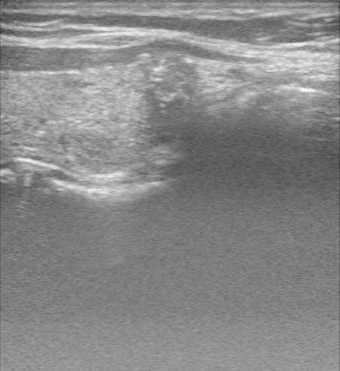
B-mode ultrasound of the thyroid.
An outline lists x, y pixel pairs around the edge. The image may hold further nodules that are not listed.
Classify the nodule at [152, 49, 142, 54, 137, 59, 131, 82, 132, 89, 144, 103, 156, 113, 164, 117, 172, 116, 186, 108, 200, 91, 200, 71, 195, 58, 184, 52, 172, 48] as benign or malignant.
Malignant.